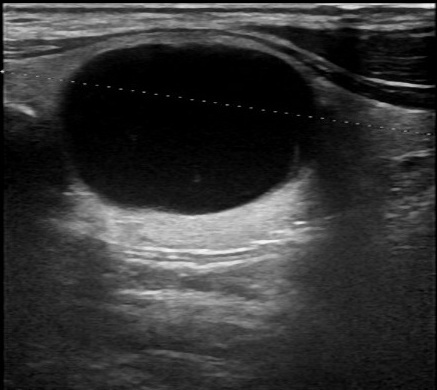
Neck ultrasound showing the thyroid, grey scale.
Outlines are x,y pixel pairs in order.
Thyroid nodule: [58,91,58,134,72,178,94,199,125,210,195,217,260,200,309,164,317,141,317,105,304,74,272,52,164,43,105,47,81,56]. Its width is about three fifths of the image's. It was benign on biopsy.